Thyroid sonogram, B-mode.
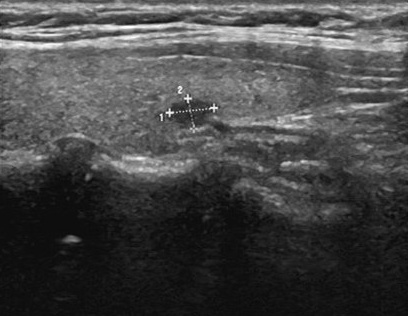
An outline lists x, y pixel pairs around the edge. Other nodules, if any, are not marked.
{"nodules": [{"outline": [221, 107, 214, 99, 206, 95, 199, 99, 195, 97, 186, 97, 172, 102, 163, 109, 157, 110, 157, 117, 175, 123, 178, 128, 192, 131, 201, 128, 212, 115]}], "biopsy": "benign"}